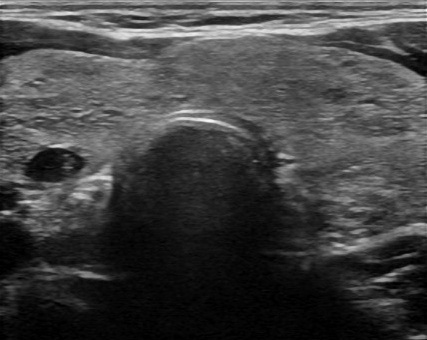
Grey-scale thyroid ultrasound image.
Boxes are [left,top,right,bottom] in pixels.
The nodule is at [24,145,87,184]. It was benign on biopsy.